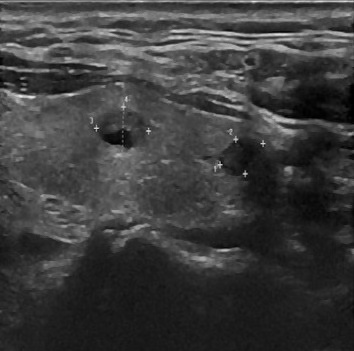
Grey-scale thyroid ultrasound image.
Calipers are visible.
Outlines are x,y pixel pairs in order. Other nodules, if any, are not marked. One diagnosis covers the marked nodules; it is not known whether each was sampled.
There are two marked nodules (left to right): [93,119,92,126,94,134,109,144,135,147,146,139,147,130,141,117,131,111,123,109,107,109,95,115]; [219,157,219,166,224,172,248,175,261,170,265,162,265,150,260,142,252,138,240,138,226,146]. The diagnosis recorded for this image is benign.